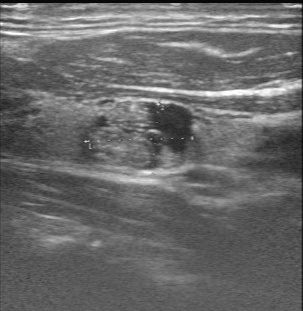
B-mode thyroid ultrasound.
The image carries calipers.
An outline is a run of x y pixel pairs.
Benign nodule (needle biopsy): 76 131 76 156 85 165 121 177 162 179 196 169 210 150 216 127 210 115 194 103 108 97 96 102 81 118.